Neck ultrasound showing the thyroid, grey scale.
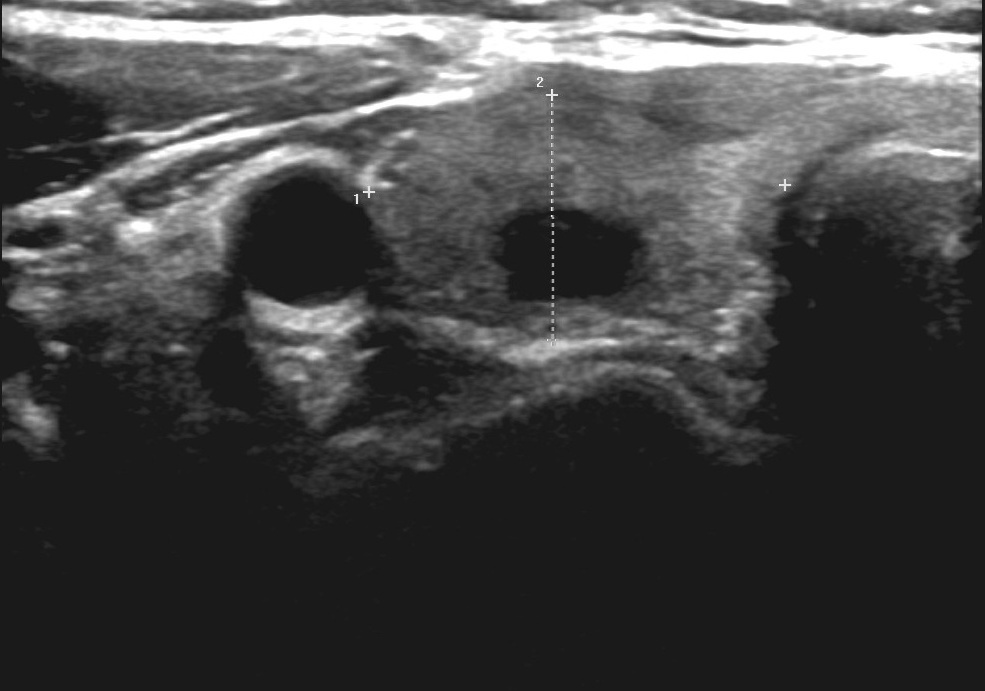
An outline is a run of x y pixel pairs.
Thyroid nodule: 491 233 487 254 494 283 502 299 524 307 575 312 619 303 646 281 654 258 651 233 640 217 604 201 529 201 509 211. Needle biopsy: malignant.